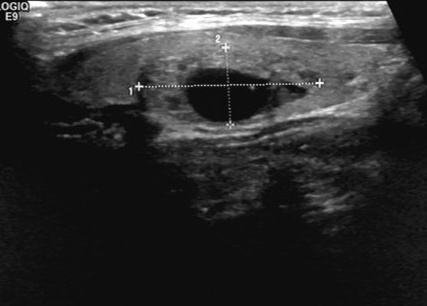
Grey-scale thyroid ultrasound image.
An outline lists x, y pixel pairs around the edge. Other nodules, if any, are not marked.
{"nodules": [{"outline": [137, 89, 141, 105, 161, 121, 223, 135, 297, 115, 311, 99, 318, 70, 303, 53, 286, 47, 193, 45, 149, 66]}], "biopsy": "benign"}